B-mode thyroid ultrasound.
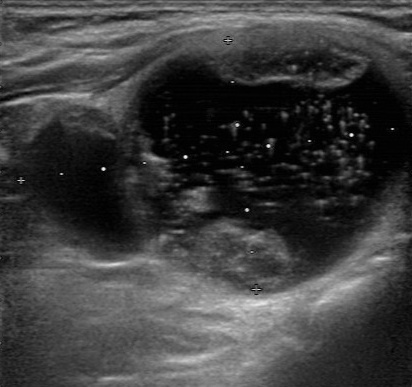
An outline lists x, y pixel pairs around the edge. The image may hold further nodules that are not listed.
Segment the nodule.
[406, 87, 388, 46, 340, 26, 191, 34, 112, 85, 46, 112, 20, 157, 22, 187, 57, 235, 91, 258, 163, 258, 256, 295, 293, 289, 346, 256, 398, 200, 410, 163]
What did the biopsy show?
Cytology from needle biopsy was benign.